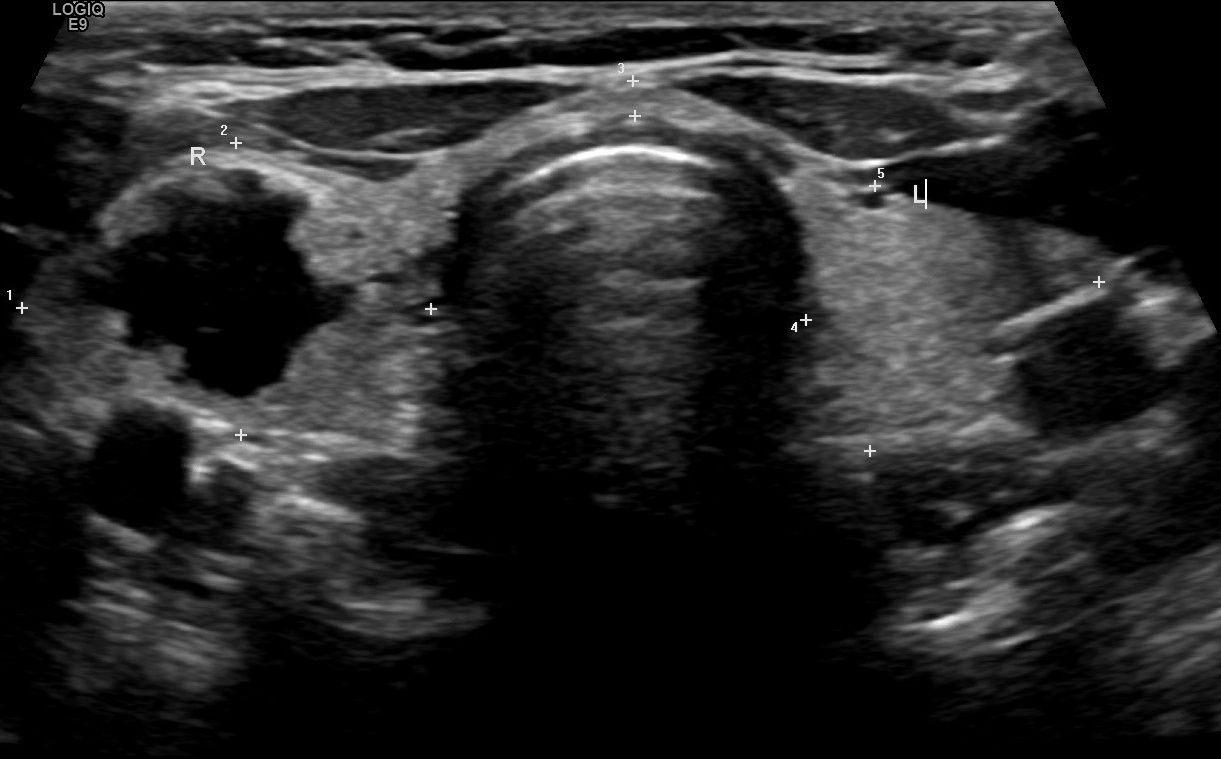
Thyroid sonogram, B-mode.
Calipers have been placed.
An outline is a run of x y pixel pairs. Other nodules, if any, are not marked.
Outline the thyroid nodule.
174 169 144 186 155 215 61 275 49 309 125 314 129 326 117 334 122 350 178 352 166 381 193 393 259 400 282 388 305 339 348 320 363 297 363 277 325 277 290 240 313 192 274 188 251 168
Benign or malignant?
One diagnosis is recorded for this image: benign.